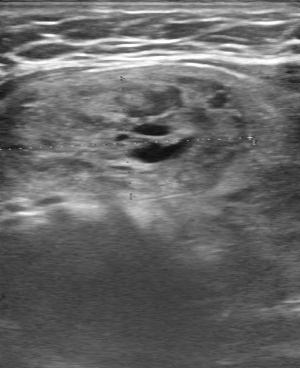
Thyroid sonogram, B-mode.
Calipers have been placed.
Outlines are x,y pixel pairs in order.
Benign nodule (needle biopsy): [248,101,230,84,186,75,62,83,31,90,5,106,2,131,15,171,47,192,144,201,183,199,222,186,234,171,250,135].